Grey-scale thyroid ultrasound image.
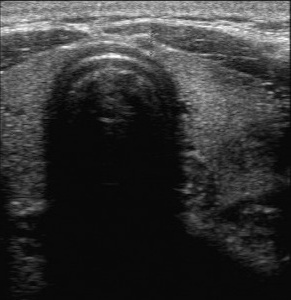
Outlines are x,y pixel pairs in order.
There is a thyroid nodule at [133,38,133,48,141,52,151,52,155,48,151,37,146,34,139,34]. Recorded diagnosis: malignant.